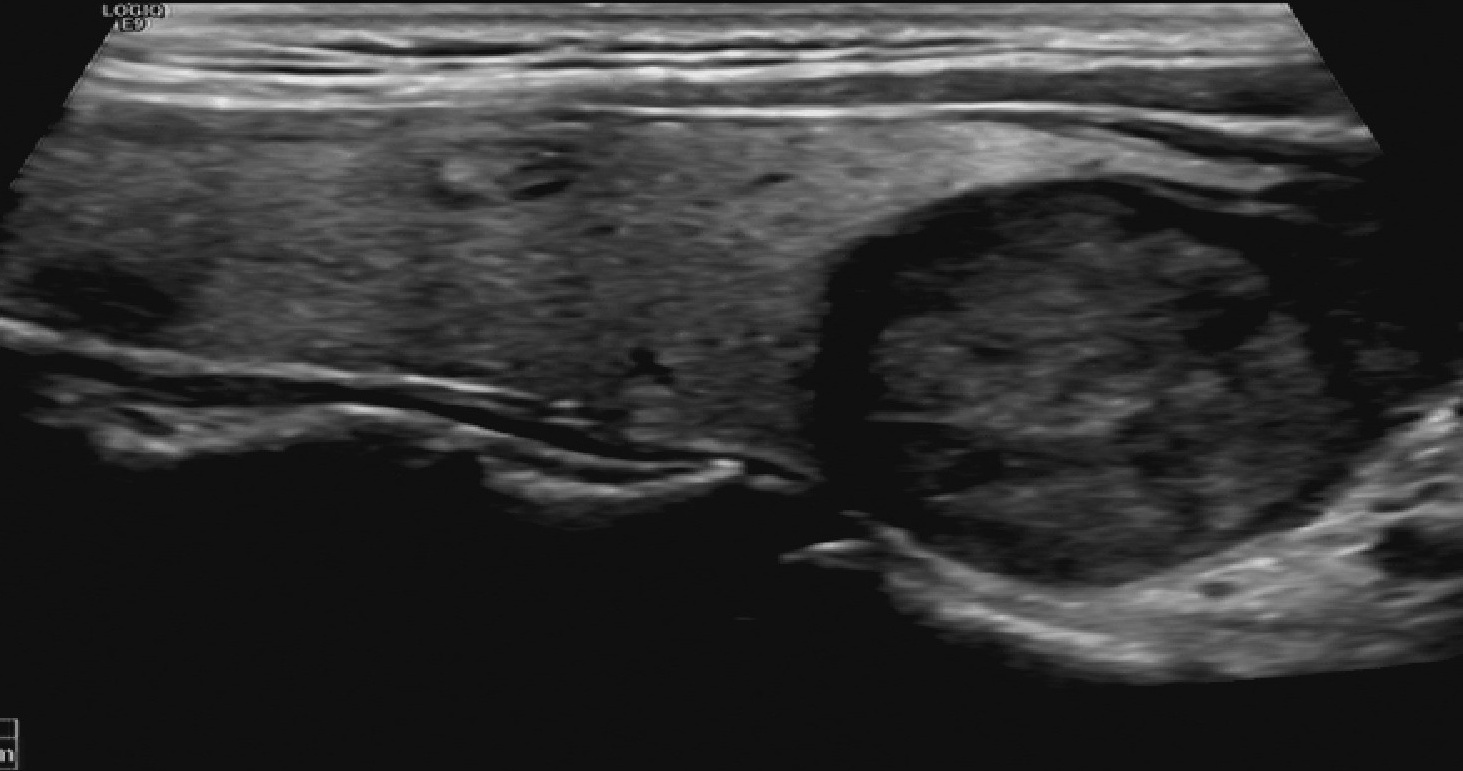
Thyroid sonogram, B-mode.
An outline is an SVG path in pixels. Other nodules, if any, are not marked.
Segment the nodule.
M821 275L808 400L824 462L852 498L944 542L1103 568L1272 525L1342 462L1359 409V357L1336 304L1252 233L1155 187L960 200L844 247Z
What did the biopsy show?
Biopsy result: benign.